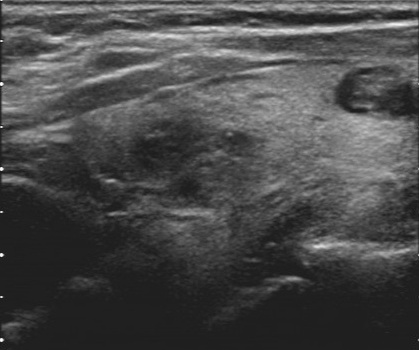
B-mode thyroid ultrasound.
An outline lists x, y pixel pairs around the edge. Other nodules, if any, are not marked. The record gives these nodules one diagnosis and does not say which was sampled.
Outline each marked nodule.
There are two marked nodules (left to right): [130, 130, 121, 150, 121, 172, 132, 193, 158, 211, 218, 211, 227, 208, 247, 186, 253, 165, 253, 141, 240, 122, 204, 109, 174, 107, 141, 121]; [346, 83, 343, 94, 348, 108, 362, 114, 400, 113, 407, 106, 412, 96, 412, 81, 403, 71, 389, 67, 375, 67, 358, 70].
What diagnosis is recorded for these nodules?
The diagnosis recorded for this image is benign.